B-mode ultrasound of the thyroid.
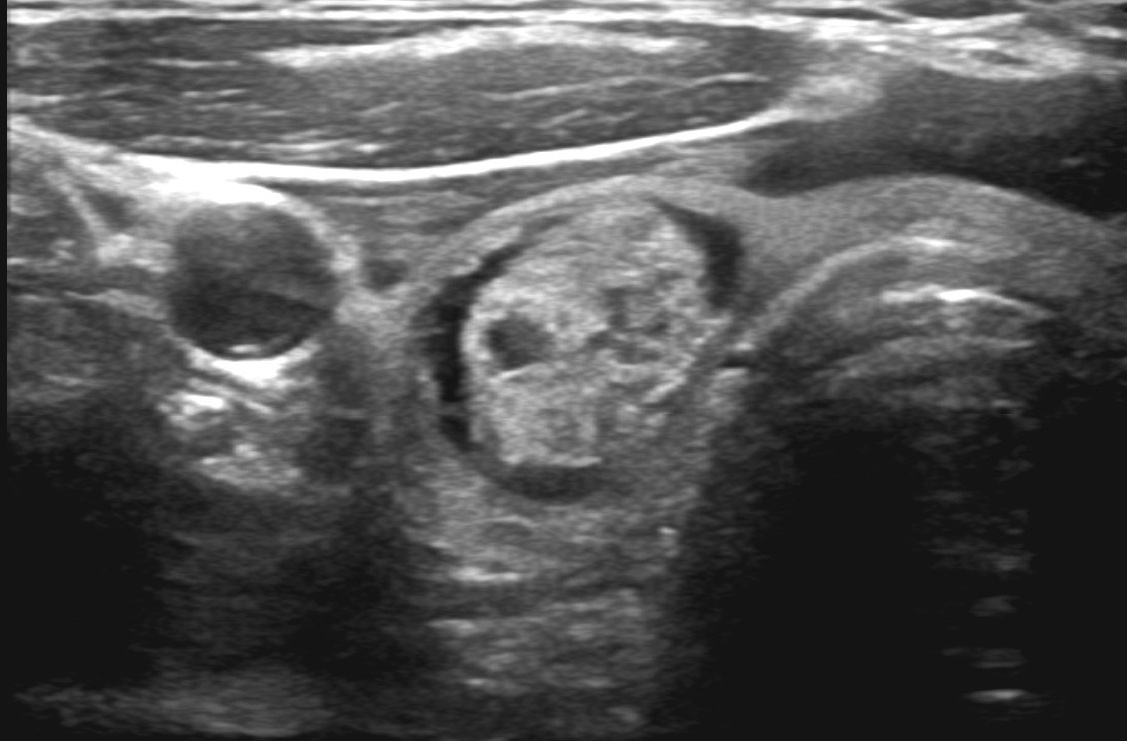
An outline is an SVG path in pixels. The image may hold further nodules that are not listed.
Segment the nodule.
M706 212L667 193L577 189L532 203L444 275L428 298L423 334L431 400L449 456L480 493L518 510L600 500L663 455L730 328L733 239Z
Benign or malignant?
Biopsy result: benign.